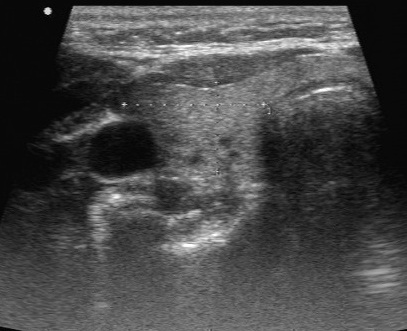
Thyroid sonogram, B-mode.
Calipers have been placed.
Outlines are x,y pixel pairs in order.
nodule: [157,132,158,155,154,166,154,188,158,205,165,215,181,217,198,210,204,222,234,218,242,156,235,140,225,132,198,144,168,132]
biopsy: benign